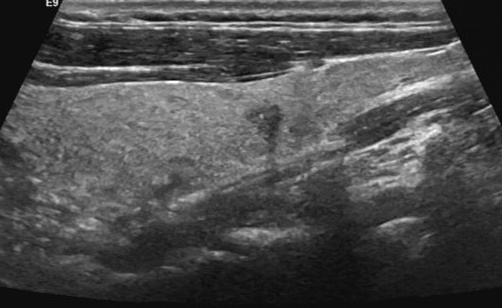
Still image from a thyroid ultrasound examination.
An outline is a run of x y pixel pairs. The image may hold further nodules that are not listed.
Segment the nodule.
247 104 242 110 242 116 246 125 267 146 278 151 279 141 283 128 283 112 279 104 271 99 264 99
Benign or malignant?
Recorded diagnosis: malignant.